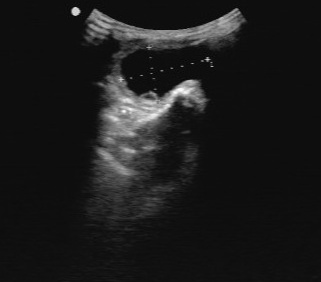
Grey-scale thyroid ultrasound image.
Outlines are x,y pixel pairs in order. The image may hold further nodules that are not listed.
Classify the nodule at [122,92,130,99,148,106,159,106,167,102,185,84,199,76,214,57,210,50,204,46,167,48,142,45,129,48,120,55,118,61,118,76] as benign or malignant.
Benign.